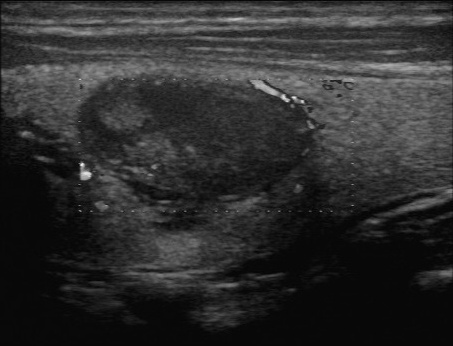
Thyroid ultrasound.
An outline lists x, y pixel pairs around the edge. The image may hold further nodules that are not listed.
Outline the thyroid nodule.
[82, 113, 83, 155, 98, 179, 119, 195, 167, 217, 210, 218, 249, 206, 287, 178, 304, 156, 307, 142, 300, 118, 289, 107, 247, 89, 118, 82, 94, 94]
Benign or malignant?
Benign.